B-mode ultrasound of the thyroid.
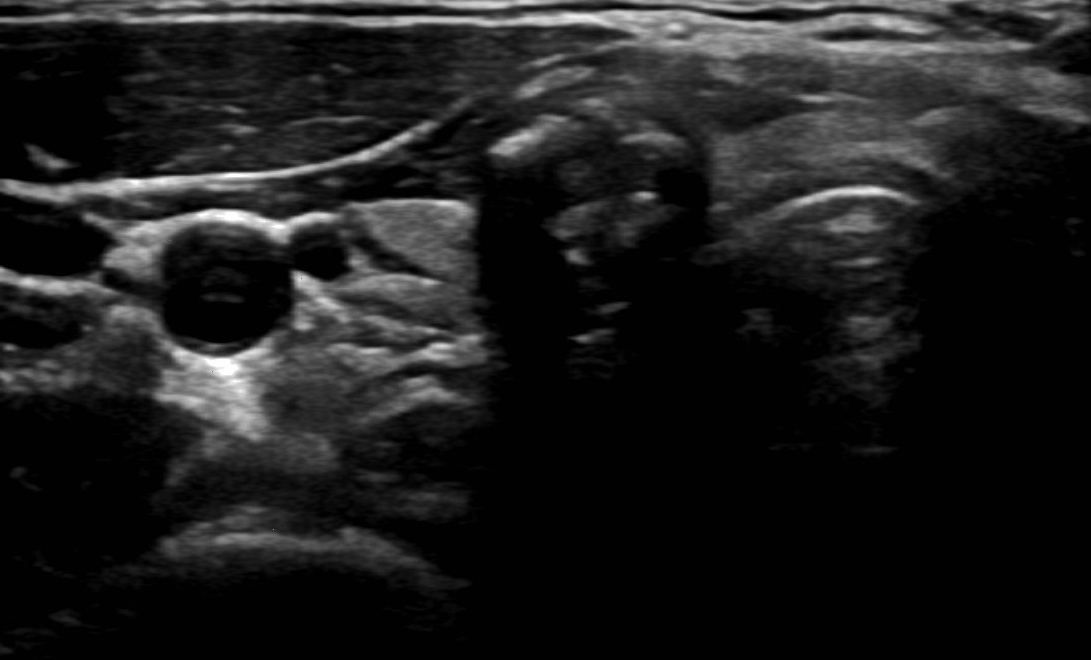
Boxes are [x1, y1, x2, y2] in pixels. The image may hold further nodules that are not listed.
{"nodules": [{"box": [465, 127, 714, 395]}], "biopsy": "malignant"}